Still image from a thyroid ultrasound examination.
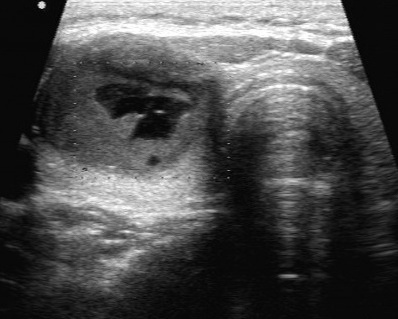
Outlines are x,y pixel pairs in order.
Biopsy-proven benign nodule at [61,49,43,71,28,114,31,141,56,163,123,183,158,182,193,165,215,139,223,120,226,82,213,61,187,48,130,32,93,36]. It spans about half of the image width.